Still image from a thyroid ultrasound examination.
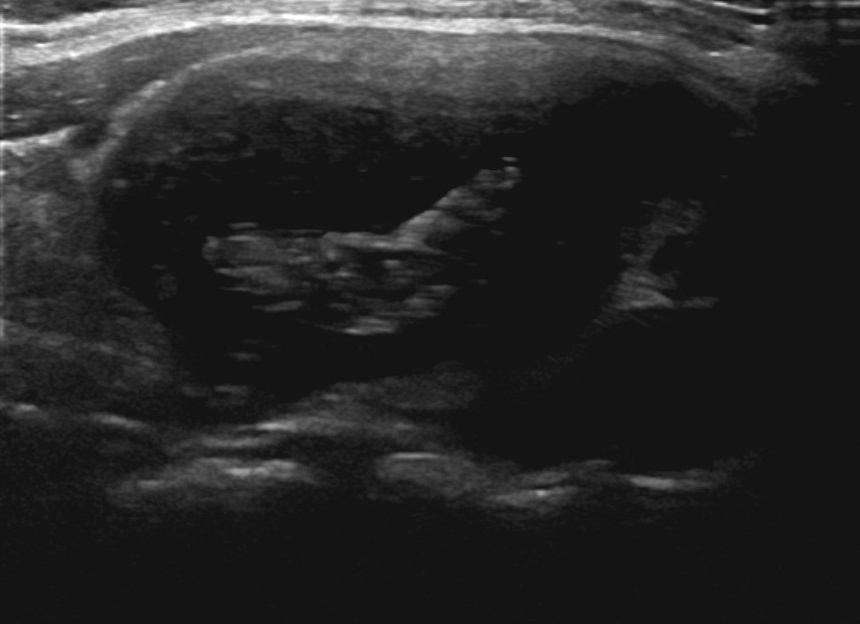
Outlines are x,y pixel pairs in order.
Ultrasound: A focal thyroid nodule is seen at [81,209,89,269,182,399,364,455,544,471,633,446,717,394,781,314,805,233,781,146,722,97,590,65,298,50,193,71,107,131].
Biopsy: benign.